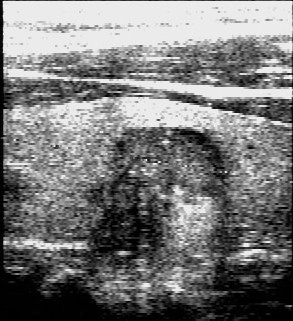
Thyroid sonogram, B-mode.
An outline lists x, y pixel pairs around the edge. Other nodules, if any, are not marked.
{"nodules": [{"outline": [125, 130, 108, 153, 94, 199, 93, 231, 103, 248, 127, 268, 166, 278, 196, 281, 217, 274, 227, 263, 227, 186, 211, 142, 198, 131, 183, 127, 138, 126]}], "biopsy": "malignant"}